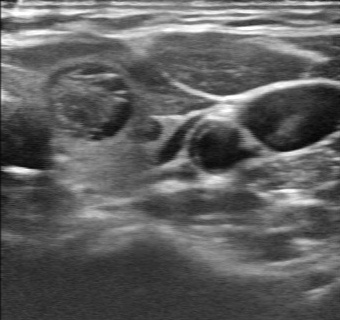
B-mode ultrasound of the thyroid.
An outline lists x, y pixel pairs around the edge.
Benign nodule (needle biopsy): [52, 68, 42, 84, 42, 104, 47, 120, 56, 132, 93, 143, 106, 142, 123, 133, 135, 112, 134, 88, 125, 70, 100, 60, 66, 62].